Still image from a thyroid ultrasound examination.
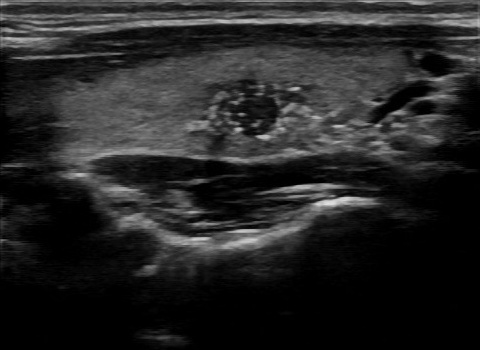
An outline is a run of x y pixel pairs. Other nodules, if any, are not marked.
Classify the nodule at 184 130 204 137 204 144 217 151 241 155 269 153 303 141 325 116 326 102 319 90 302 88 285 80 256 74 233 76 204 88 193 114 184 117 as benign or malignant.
Cytology from needle biopsy was malignant.